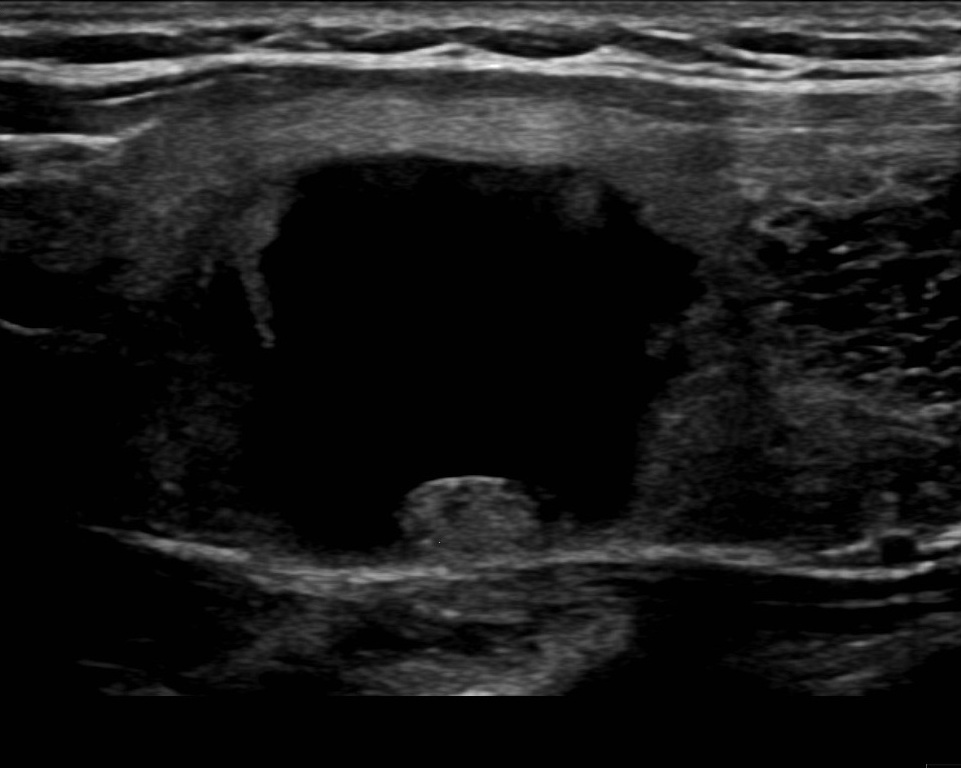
B-mode ultrasound of the thyroid.
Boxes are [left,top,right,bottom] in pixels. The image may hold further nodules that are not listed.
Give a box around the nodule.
[122,140,961,578]
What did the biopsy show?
Benign.